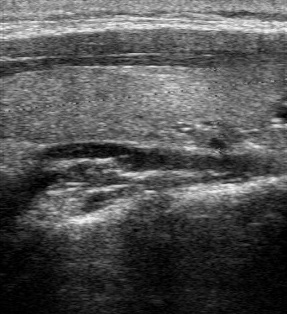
Neck ultrasound showing the thyroid, grey scale.
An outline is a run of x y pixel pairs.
Finding: There is a thyroid nodule at 155 131 157 138 165 143 206 149 222 154 242 151 248 141 246 133 235 122 220 116 179 116 172 118 158 127.
Biopsy outcome: benign.